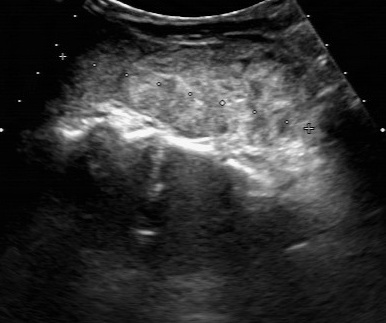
Grey-scale thyroid ultrasound image.
Calipers have been placed.
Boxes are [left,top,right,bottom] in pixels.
nodule: [124,46,312,145]
biopsy: benign